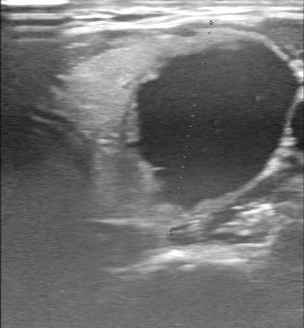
Thyroid sonogram, B-mode.
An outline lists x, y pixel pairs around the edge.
Thyroid nodule: [303, 48, 261, 27, 212, 19, 171, 27, 124, 85, 97, 141, 114, 196, 137, 232, 176, 248, 263, 244, 304, 211]. Its width is about two thirds of the image's. It was benign on biopsy.